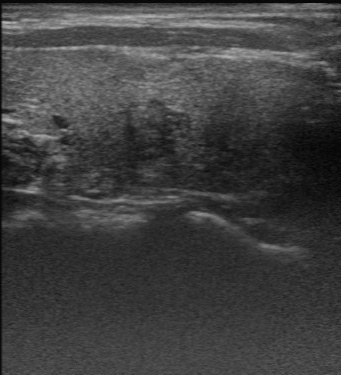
Grey-scale thyroid ultrasound image.
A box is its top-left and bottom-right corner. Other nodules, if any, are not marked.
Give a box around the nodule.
(50, 95), (211, 187)
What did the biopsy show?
Malignant.